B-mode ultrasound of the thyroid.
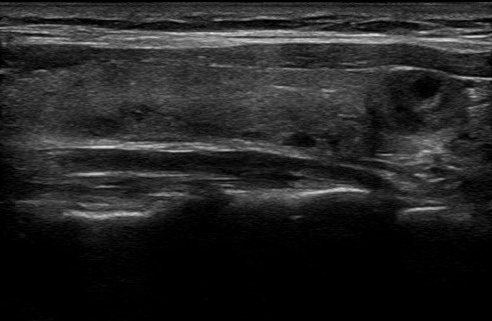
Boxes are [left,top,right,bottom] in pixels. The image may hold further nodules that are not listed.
A thyroid nodule, benign on biopsy, at [363,67,476,137].